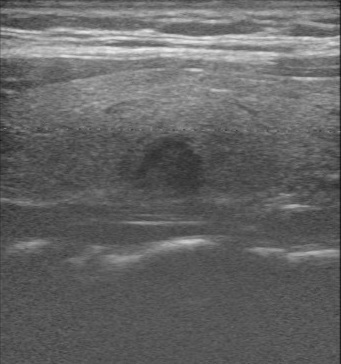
Thyroid sonogram, B-mode.
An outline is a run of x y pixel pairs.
nodule: 109 172 129 199 144 203 182 203 202 206 212 190 203 141 196 130 181 128 176 121 168 117 158 117 134 136 115 160
biopsy: malignant